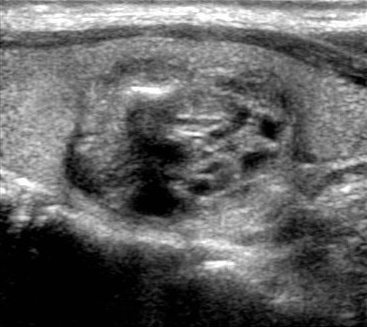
Neck ultrasound showing the thyroid, grey scale.
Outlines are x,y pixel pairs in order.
Findings: A focal thyroid nodule is seen at [59,159,66,186,105,209,155,221,263,200,289,181,300,149,303,104,287,78,265,65,188,54,126,54,89,71].
Cytology: benign.